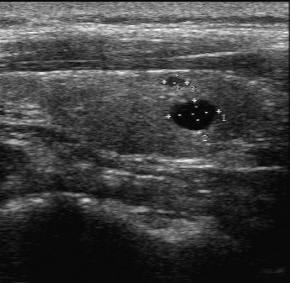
Thyroid sonogram, B-mode.
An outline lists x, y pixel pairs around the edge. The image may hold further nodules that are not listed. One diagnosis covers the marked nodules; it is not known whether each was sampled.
{"nodules": [{"outline": [159, 79, 161, 82, 171, 86, 191, 84, 190, 81, 176, 75, 165, 75]}, {"outline": [173, 102, 172, 119, 177, 124, 196, 132, 210, 132, 217, 121, 217, 107, 212, 100, 200, 100, 191, 98]}], "recorded_diagnosis": "benign"}